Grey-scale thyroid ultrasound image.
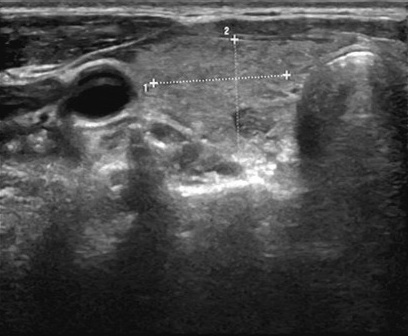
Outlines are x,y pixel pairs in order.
Malignant nodule: [278,122,269,113,257,109,251,105,245,108,232,110,230,114,233,122,234,131,238,136,246,141,269,134,272,128].